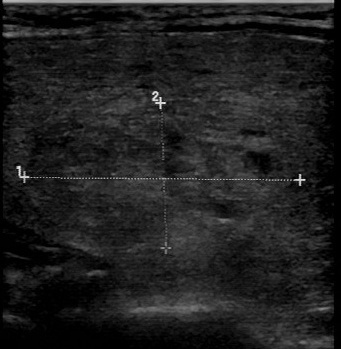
B-mode thyroid ultrasound.
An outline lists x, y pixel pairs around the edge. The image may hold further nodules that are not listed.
{"nodules": [{"outline": [20, 174, 45, 234, 71, 251, 123, 266, 204, 266, 250, 251, 285, 222, 298, 187, 288, 150, 238, 114, 176, 96, 116, 96, 67, 117, 33, 141]}], "biopsy": "benign"}